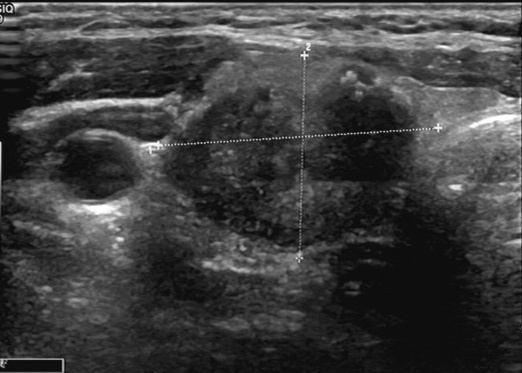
Neck ultrasound showing the thyroid, grey scale.
The image carries calipers.
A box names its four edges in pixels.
A focal thyroid nodule is seen at left=161, top=64, right=420, bottom=254. Malignant on needle biopsy.